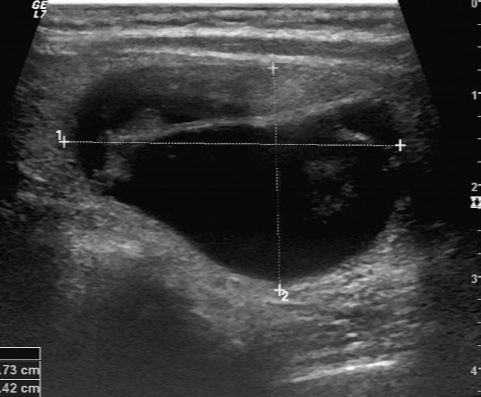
Thyroid sonogram, B-mode.
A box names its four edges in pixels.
Thyroid nodule: left=62, top=63, right=403, bottom=285. It spans about three quarters of the image width. Needle biopsy: benign.